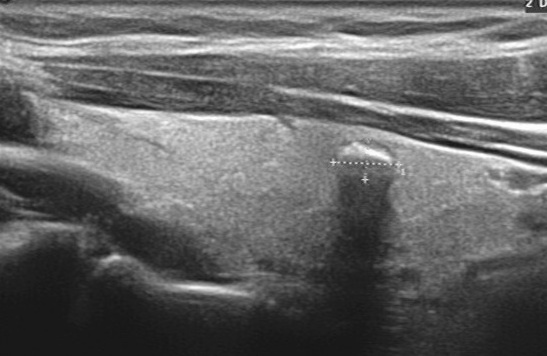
Neck ultrasound showing the thyroid, grey scale.
Calipers have been placed.
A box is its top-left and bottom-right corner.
Nodule: (333, 141), (394, 186)
Biopsy result: benign